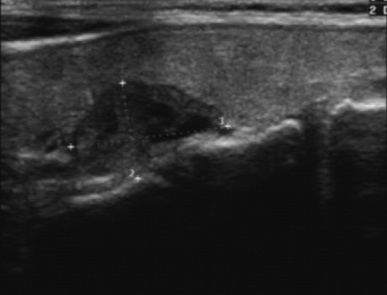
B-mode ultrasound of the thyroid.
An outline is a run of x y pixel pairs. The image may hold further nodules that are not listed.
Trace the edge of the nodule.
24 148 43 154 64 153 98 179 126 180 227 138 239 121 216 105 198 99 184 85 122 79 106 88 85 110 42 131
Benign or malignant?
Malignant.